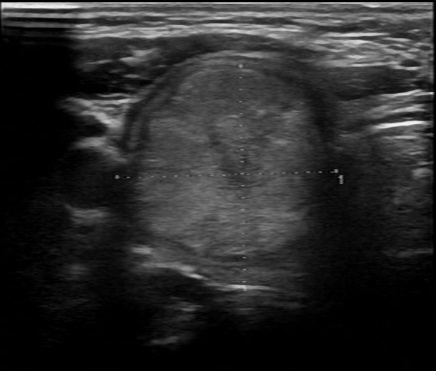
Neck ultrasound showing the thyroid, grey scale.
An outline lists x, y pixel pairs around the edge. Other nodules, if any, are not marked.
{"nodules": [{"outline": [186, 64, 148, 89, 127, 124, 128, 191, 138, 221, 168, 246, 212, 259, 268, 259, 289, 249, 319, 210, 330, 166, 328, 122, 313, 89, 258, 57]}], "biopsy": "benign"}